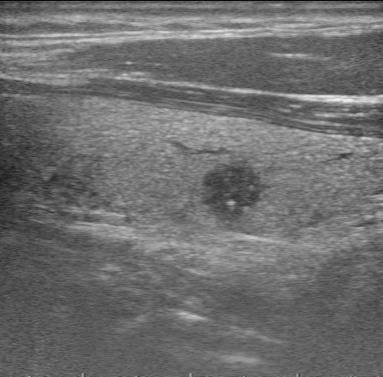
Grey-scale thyroid ultrasound image.
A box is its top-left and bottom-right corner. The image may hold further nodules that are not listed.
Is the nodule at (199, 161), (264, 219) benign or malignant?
Malignant.